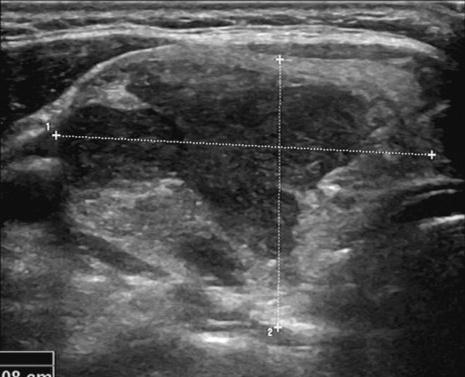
Still image from a thyroid ultrasound examination.
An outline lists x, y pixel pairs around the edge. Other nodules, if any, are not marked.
{"nodules": [{"outline": [52, 133, 58, 192, 77, 226, 189, 289, 246, 301, 281, 297, 368, 235, 438, 156, 442, 140, 421, 112, 376, 85, 218, 54, 113, 63, 69, 99]}], "biopsy": "benign"}